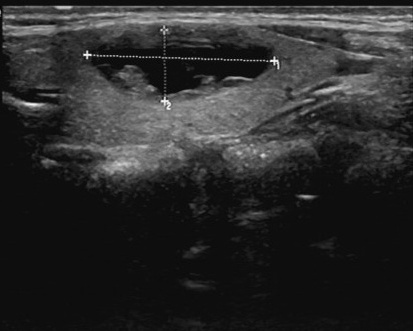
B-mode ultrasound of the thyroid.
Calipers have been placed.
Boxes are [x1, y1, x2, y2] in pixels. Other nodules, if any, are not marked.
Thyroid nodule: [90, 23, 267, 97]. Needle biopsy: benign.